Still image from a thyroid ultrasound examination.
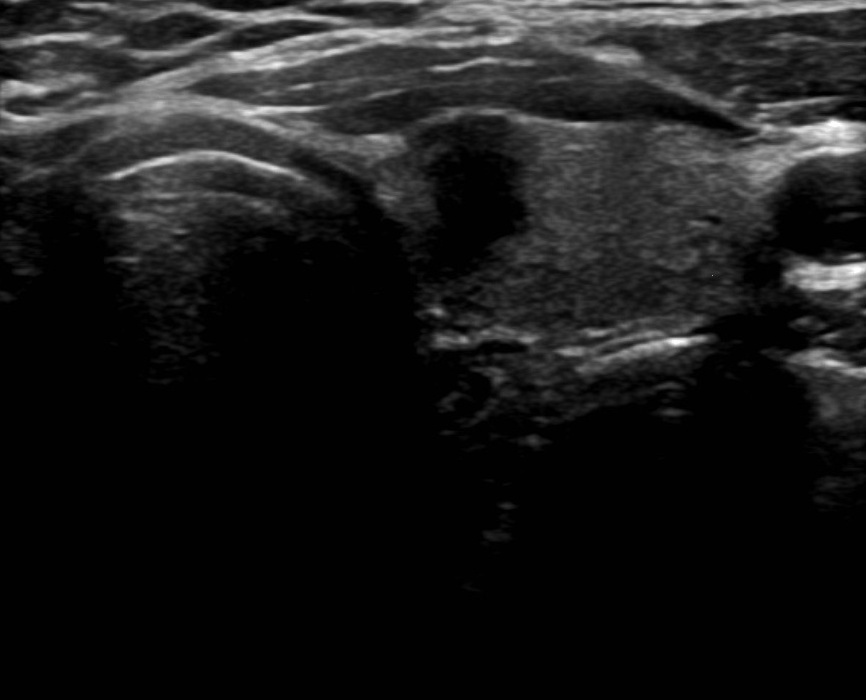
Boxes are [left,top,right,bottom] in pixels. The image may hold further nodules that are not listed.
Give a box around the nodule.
[407,106,545,289]
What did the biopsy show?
It was malignant on biopsy.